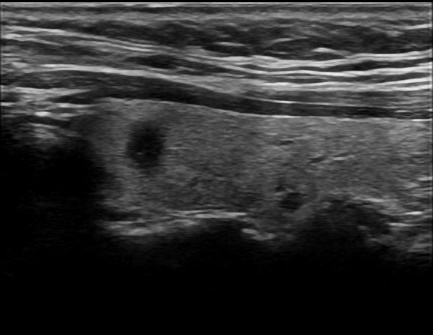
B-mode thyroid ultrasound.
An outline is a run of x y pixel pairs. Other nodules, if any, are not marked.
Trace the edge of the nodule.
134 121 127 129 124 136 123 149 130 165 142 171 156 170 167 162 166 134 161 123
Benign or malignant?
It was malignant on biopsy.